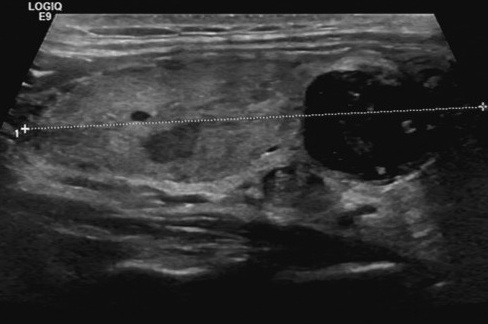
B-mode thyroid ultrasound.
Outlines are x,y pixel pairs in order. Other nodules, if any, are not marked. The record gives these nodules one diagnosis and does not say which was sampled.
There are two marked nodules (left to right): [297,115,283,90,216,85,151,96,116,109,101,136,117,164,188,186,253,172,288,155,300,140]; [294,90,301,144,318,169,394,189,433,178,475,137,477,111,462,77,440,62,412,54,370,53,342,58,320,69]. One diagnosis is recorded for this image: benign.